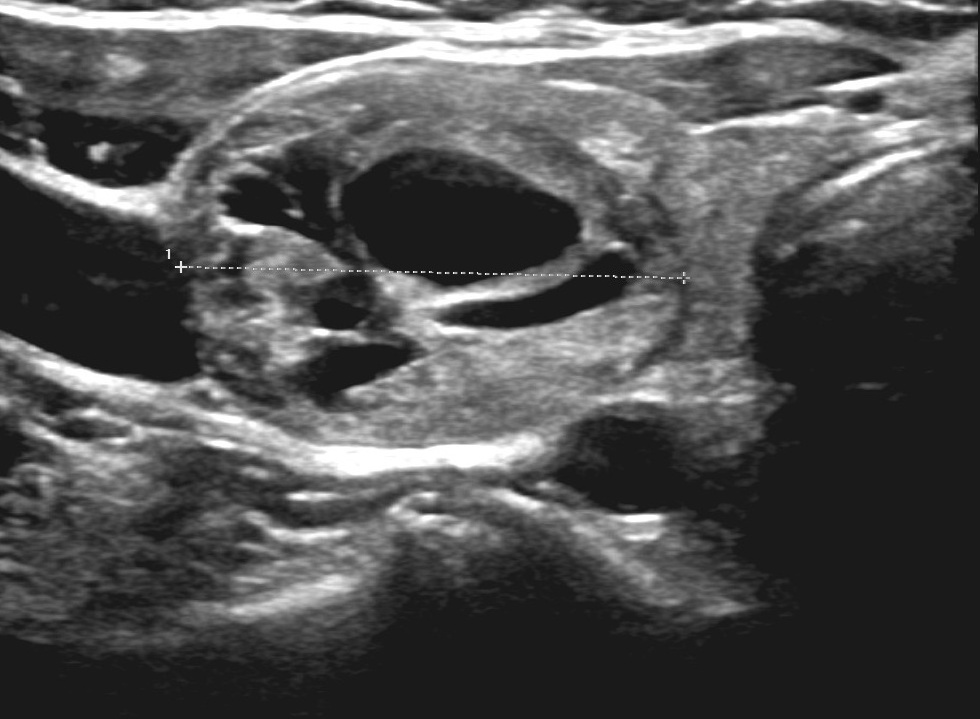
Neck ultrasound showing the thyroid, grey scale.
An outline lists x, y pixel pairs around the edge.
Nodule: [189, 158, 172, 221, 184, 311, 236, 399, 267, 423, 451, 440, 528, 432, 616, 397, 681, 325, 688, 273, 632, 172, 602, 142, 488, 80, 354, 77, 241, 110]
Biopsy result: benign